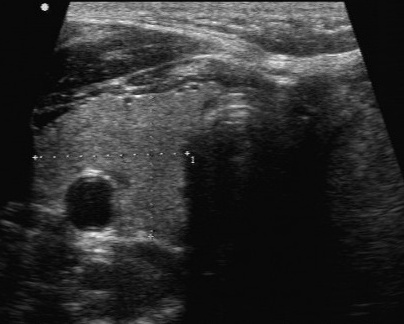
Thyroid sonogram, B-mode.
Calipers have been placed.
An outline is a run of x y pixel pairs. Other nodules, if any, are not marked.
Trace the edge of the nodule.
282 108 286 127 291 134 311 145 331 145 360 122 358 115 344 114 338 105 334 95 319 87 307 85 294 87
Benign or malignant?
Malignant.